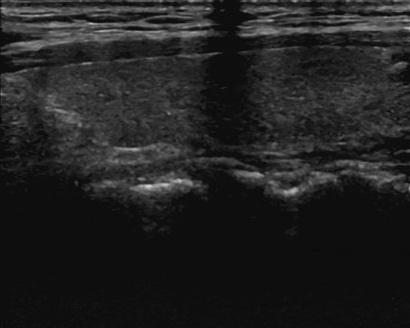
Thyroid sonogram, B-mode.
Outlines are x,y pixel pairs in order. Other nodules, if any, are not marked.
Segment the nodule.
[198,115,197,122,201,133,227,147,243,148,261,144,267,140,271,134,272,123,268,116,257,105,249,101,218,98,207,103]
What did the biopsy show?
Malignant.